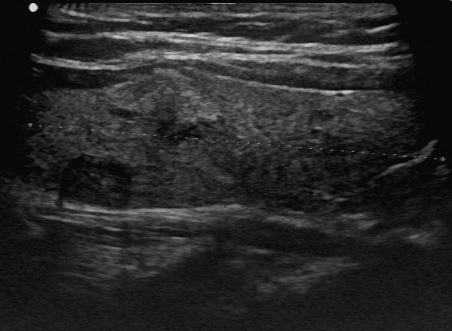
B-mode thyroid ultrasound.
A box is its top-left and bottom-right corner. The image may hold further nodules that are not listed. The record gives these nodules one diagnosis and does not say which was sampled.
Location 1: (59, 159), (140, 206)
Location 2: (127, 79), (210, 124)
Diagnosis: benign (for the image as a whole)